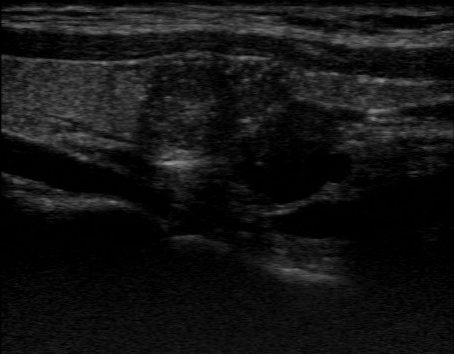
Neck ultrasound showing the thyroid, grey scale.
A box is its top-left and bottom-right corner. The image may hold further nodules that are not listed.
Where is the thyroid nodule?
(129, 51), (242, 163)
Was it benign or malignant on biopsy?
Malignant on needle biopsy.